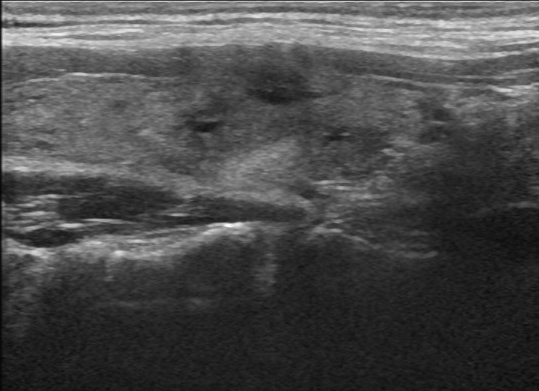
B-mode thyroid ultrasound.
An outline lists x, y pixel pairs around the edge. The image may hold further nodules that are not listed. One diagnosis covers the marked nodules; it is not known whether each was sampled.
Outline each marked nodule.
A lobed area that may be several touching nodules is marked at [159, 131, 165, 142, 214, 159, 237, 159, 294, 139, 308, 171, 337, 180, 375, 177, 389, 170, 395, 144, 385, 131, 318, 114, 309, 101, 336, 94, 344, 81, 292, 64, 246, 66, 238, 71, 241, 92, 231, 100, 172, 109].
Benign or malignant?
The diagnosis recorded for this image is benign.